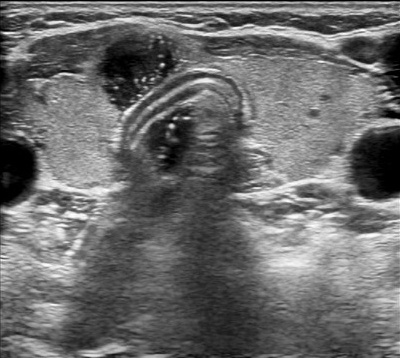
Thyroid sonogram, B-mode.
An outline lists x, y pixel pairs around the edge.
A nodule is marked at [172, 40, 161, 34, 142, 30, 129, 33, 111, 42, 100, 52, 94, 68, 109, 100, 114, 106, 123, 110, 133, 106, 173, 72, 179, 52]. Its width is about a fifth of the image's. Cytology from needle biopsy was malignant.